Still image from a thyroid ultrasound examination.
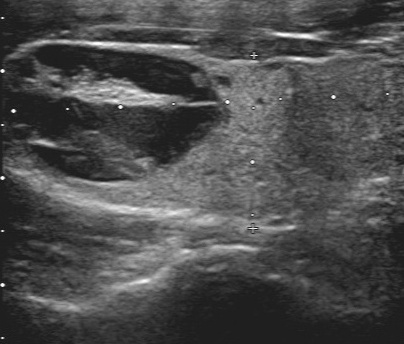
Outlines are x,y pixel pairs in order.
Malignant nodule (needle biopsy): [1,71,1,96,14,140,57,184,64,179,128,181,171,171,223,137,233,121,233,78,165,52,40,41,7,58].